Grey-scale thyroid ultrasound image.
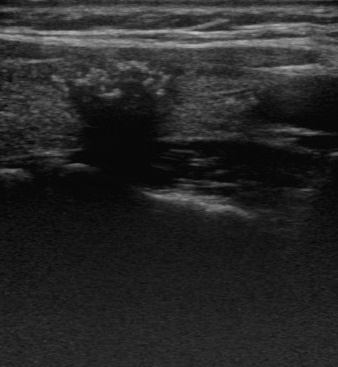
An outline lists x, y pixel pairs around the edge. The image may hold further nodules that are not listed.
{"nodules": [{"outline": [52, 79, 53, 90, 61, 99, 86, 107, 167, 108, 181, 102, 184, 91, 182, 79, 169, 68, 155, 61, 132, 57, 97, 57, 72, 62, 58, 68]}], "biopsy": "malignant"}